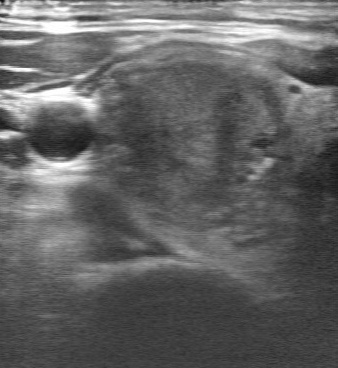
B-mode thyroid ultrasound.
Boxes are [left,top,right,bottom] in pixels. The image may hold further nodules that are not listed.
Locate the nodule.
[95,53,309,253]
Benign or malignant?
Malignant.